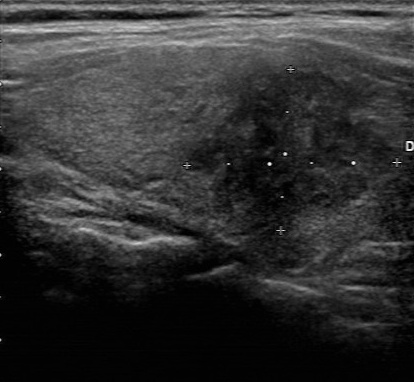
Thyroid sonogram, B-mode.
The image carries calipers.
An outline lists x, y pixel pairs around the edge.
Ultrasound: The nodule is at [182, 155, 183, 171, 211, 174, 208, 202, 230, 234, 272, 243, 285, 238, 309, 212, 327, 211, 335, 218, 372, 194, 380, 178, 411, 171, 414, 163, 410, 149, 390, 145, 371, 130, 377, 120, 369, 110, 376, 89, 362, 93, 308, 65, 263, 62, 228, 71, 227, 112]. Its width is about three fifths of the image's.
Biopsy: malignant.